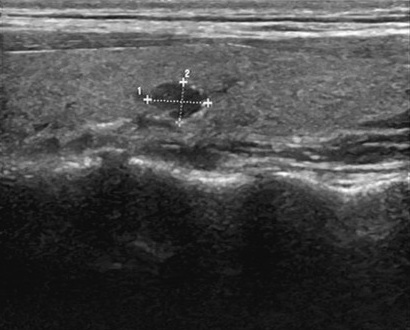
Grey-scale thyroid ultrasound image.
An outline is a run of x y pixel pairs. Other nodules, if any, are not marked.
A nodule is marked at 147 95 151 105 164 116 174 121 190 121 202 111 208 102 203 92 179 82 166 81 156 85. Biopsy result: malignant.